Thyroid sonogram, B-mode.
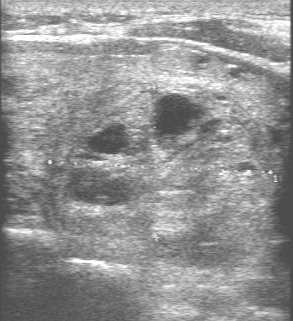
Calipers have been placed.
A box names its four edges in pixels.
The nodule is at left=48, top=78, right=275, bottom=245. It was benign on biopsy.